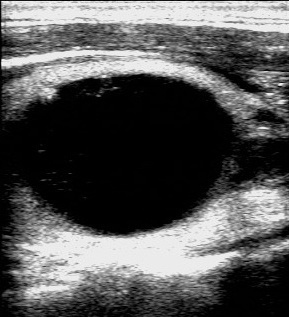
B-mode ultrasound of the thyroid.
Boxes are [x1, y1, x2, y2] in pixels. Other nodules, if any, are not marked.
{"nodules": [{"box": [11, 72, 234, 234]}], "biopsy": "benign"}